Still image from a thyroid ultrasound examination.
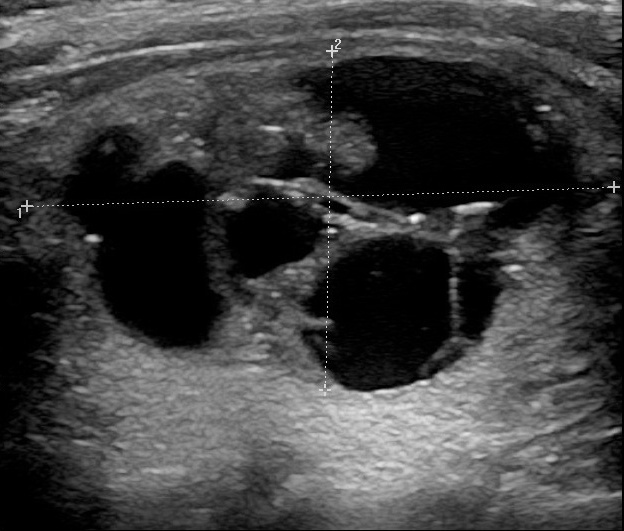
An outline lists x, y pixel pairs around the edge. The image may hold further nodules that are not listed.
{"nodules": [{"outline": [617, 181, 598, 134, 515, 71, 365, 43, 107, 90, 28, 161, 19, 215, 68, 301, 120, 339, 318, 399, 440, 383, 483, 361, 609, 222]}], "biopsy": "benign"}